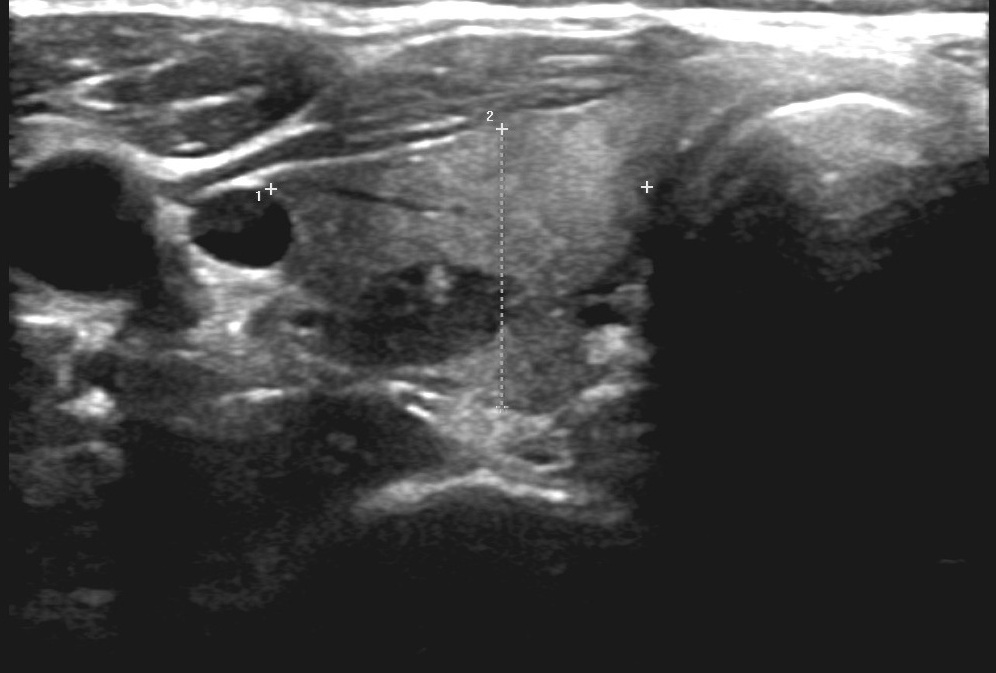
Still image from a thyroid ultrasound examination.
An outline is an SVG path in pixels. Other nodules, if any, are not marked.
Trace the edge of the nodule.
M532 287L514 268L439 257L392 264L368 275L350 291L334 333L342 347L365 365L424 369L489 345L530 300Z
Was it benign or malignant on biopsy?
It was benign on biopsy.